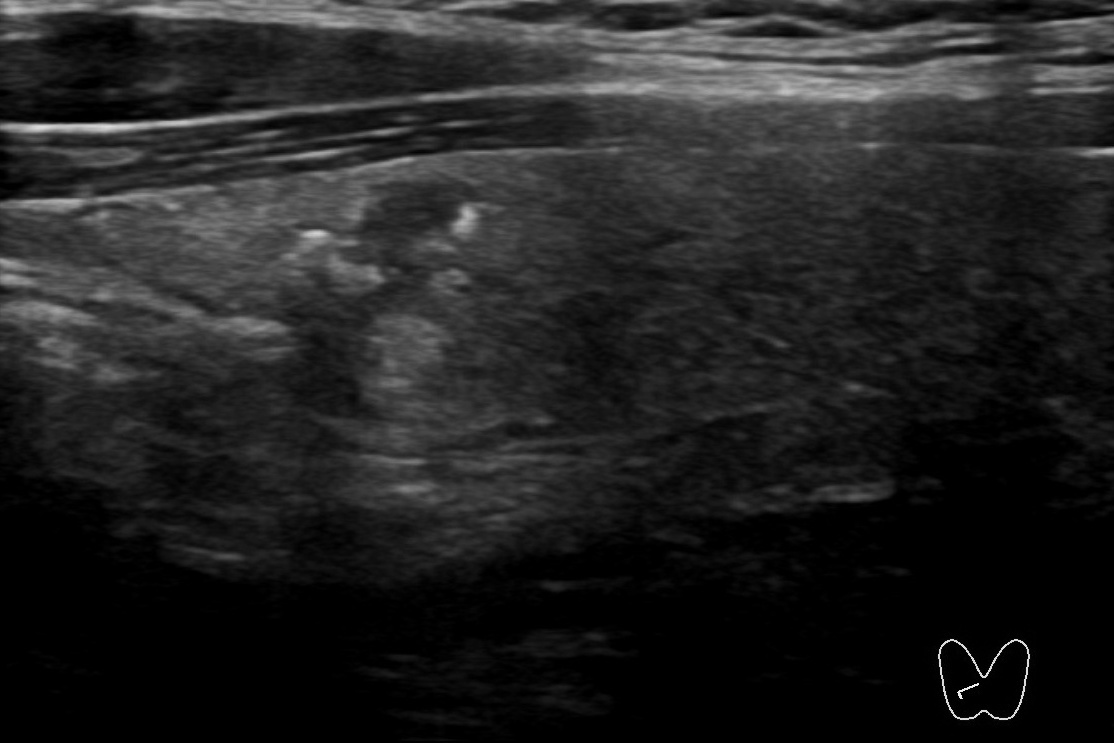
B-mode ultrasound of the thyroid.
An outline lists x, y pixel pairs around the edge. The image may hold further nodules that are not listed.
{"nodules": [{"outline": [511, 201, 468, 180, 417, 178, 372, 195, 334, 224, 292, 233, 281, 251, 283, 278, 302, 295, 330, 303, 438, 296, 463, 285, 490, 239, 510, 218]}], "biopsy": "malignant"}